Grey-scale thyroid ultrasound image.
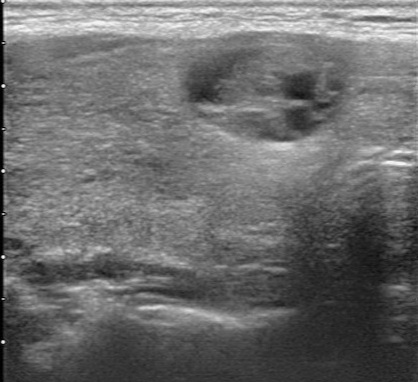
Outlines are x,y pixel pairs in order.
nodule: [187,74,186,89,191,110,210,127,239,141,288,141,305,136,333,112,340,86,333,62,321,55,301,50,226,52,197,64]
biopsy: benign